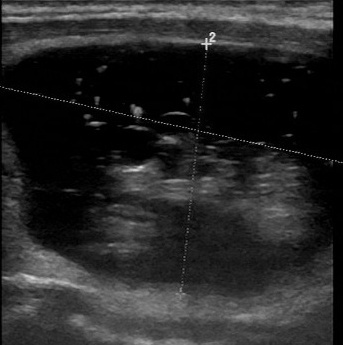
Still image from a thyroid ultrasound examination.
Calipers are visible.
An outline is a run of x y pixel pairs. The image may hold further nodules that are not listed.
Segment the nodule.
0 56 4 173 25 237 45 258 98 284 178 296 265 296 297 289 319 271 332 237 320 52 148 35
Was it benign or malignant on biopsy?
Benign.